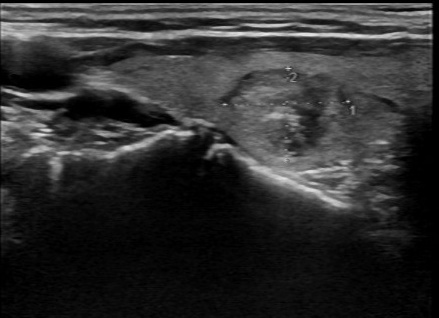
Neck ultrasound showing the thyroid, grey scale.
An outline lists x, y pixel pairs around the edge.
Nodule: [213, 98, 271, 154, 286, 159, 307, 155, 327, 142, 355, 139, 371, 131, 381, 114, 398, 113, 397, 103, 388, 95, 347, 85, 326, 72, 309, 74, 290, 65, 245, 72, 235, 77, 231, 88]
Biopsy result: benign